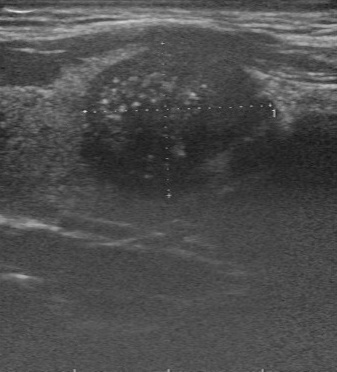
B-mode ultrasound of the thyroid.
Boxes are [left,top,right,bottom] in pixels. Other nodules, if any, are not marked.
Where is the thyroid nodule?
[78,43,289,207]
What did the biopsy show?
Biopsy result: malignant.